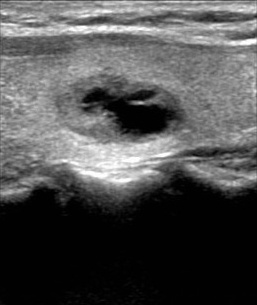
Still image from a thyroid ultrasound examination.
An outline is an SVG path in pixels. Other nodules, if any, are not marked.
Benign nodule (needle biopsy): M53 89L54 127L96 146L155 145L186 139L199 132L183 95L160 84L135 81L111 66L104 65L67 76Z. Its width is about three fifths of the image's.